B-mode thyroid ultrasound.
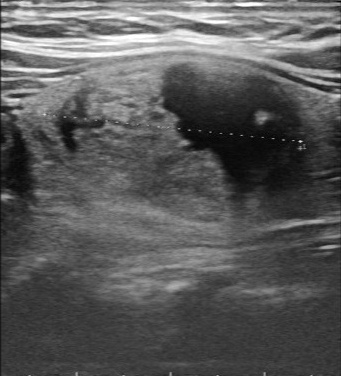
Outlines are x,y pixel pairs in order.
Location: [26,122,42,159,64,178,123,204,200,225,312,220,329,178,321,133,287,83,236,63,163,62,83,72,49,93]
Cytology: malignant